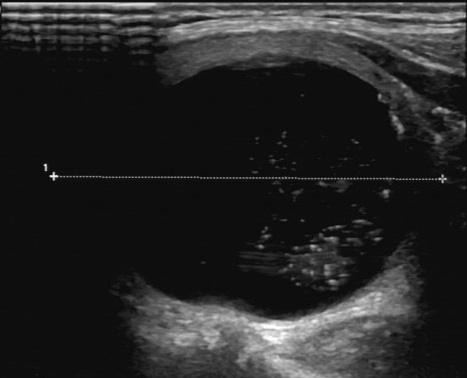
Still image from a thyroid ultrasound examination.
Calipers have been placed.
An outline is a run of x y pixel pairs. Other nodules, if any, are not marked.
A thyroid nodule, benign on biopsy, at 67 120 51 153 51 178 85 242 138 284 186 306 290 320 351 305 426 251 445 223 446 150 433 123 391 84 319 59 260 53 106 95.